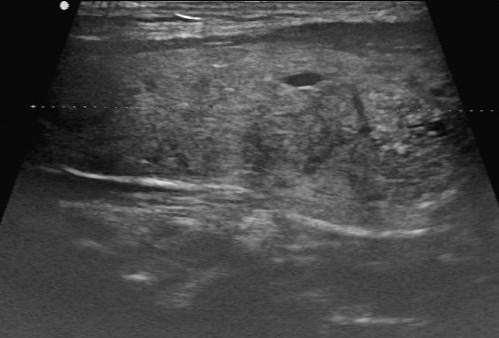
Still image from a thyroid ultrasound examination.
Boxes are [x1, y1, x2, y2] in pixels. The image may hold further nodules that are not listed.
Location: [100, 42, 452, 199]
Cytology: benign